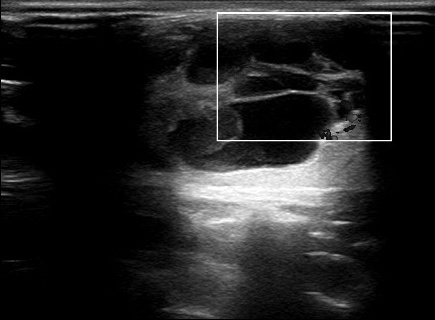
Ultrasound image of the thyroid gland.
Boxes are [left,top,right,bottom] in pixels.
nodule: [166,41,373,170]
biopsy: benign